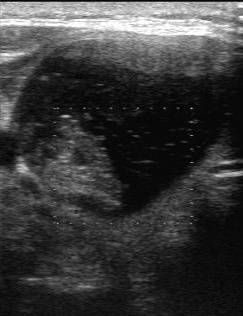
Neck ultrasound showing the thyroid, grey scale.
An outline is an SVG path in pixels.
Location: M243 44L205 36L109 32L50 47L16 99L11 129L23 165L67 209L109 221L142 213L242 130Z
Cytology: benign